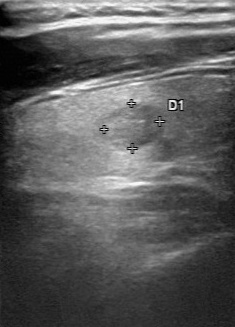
Neck ultrasound showing the thyroid, grey scale.
Calipers have been placed.
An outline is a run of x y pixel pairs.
A nodule is marked at 165 116 160 107 152 103 120 103 101 110 94 117 92 134 99 143 111 148 123 151 136 151 153 145 162 138 165 126. Cytology from needle biopsy was benign.